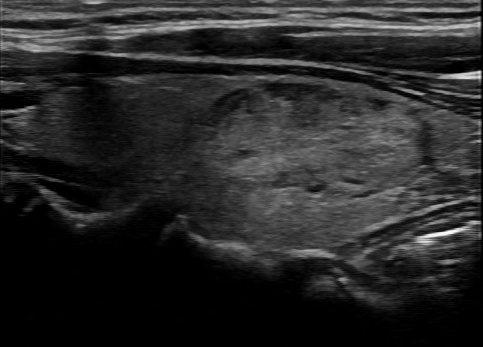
B-mode thyroid ultrasound.
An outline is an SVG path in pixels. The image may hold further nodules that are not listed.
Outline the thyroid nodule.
M172 156L171 203L195 234L211 242L230 240L252 254L325 252L390 216L475 194L463 169L442 159L444 137L428 122L427 111L404 99L337 90L322 80L255 78L190 115Z
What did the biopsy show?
Benign on needle biopsy.